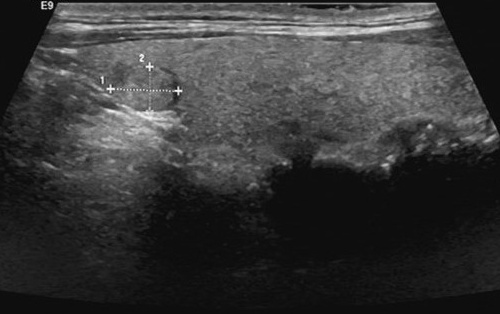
B-mode ultrasound of the thyroid.
Calipers are visible.
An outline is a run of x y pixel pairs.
Ultrasound: A focal thyroid nodule is seen at 114 64 110 76 110 87 117 102 135 111 143 113 168 111 180 102 184 94 181 78 157 61 137 62 133 64 129 60 120 60. Its width is about a sixth of the image's.
Biopsy: benign.